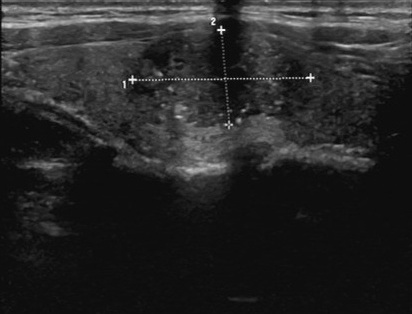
B-mode ultrasound of the thyroid.
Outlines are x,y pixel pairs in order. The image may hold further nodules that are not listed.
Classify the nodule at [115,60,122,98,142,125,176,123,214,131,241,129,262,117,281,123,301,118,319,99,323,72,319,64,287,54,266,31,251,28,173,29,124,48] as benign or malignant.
Malignant on needle biopsy.